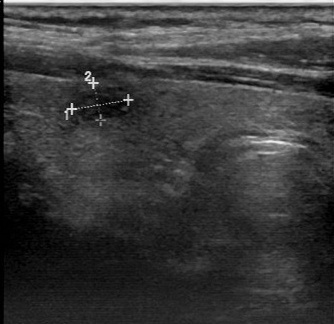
B-mode ultrasound of the thyroid.
Calipers are visible.
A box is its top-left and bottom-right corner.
Benign nodule (needle biopsy): (67, 76), (128, 126). Its width is about a sixth of the image's.